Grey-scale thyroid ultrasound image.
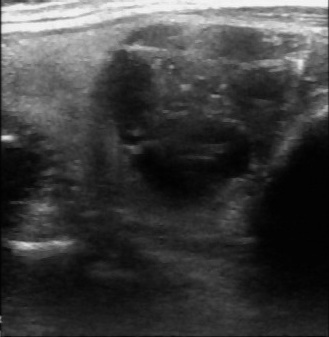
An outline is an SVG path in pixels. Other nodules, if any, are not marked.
Malignant nodule (needle biopsy): M301 48L241 23L151 22L131 30L103 57L94 81L97 114L136 178L158 201L176 210L215 205L248 188L288 134L309 89L310 57Z. It spans about two thirds of the image width.